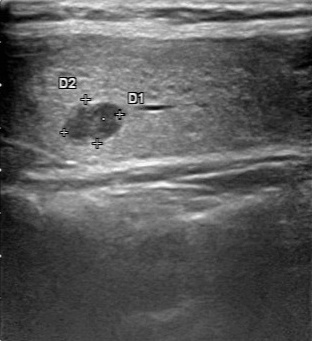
Still image from a thyroid ultrasound examination.
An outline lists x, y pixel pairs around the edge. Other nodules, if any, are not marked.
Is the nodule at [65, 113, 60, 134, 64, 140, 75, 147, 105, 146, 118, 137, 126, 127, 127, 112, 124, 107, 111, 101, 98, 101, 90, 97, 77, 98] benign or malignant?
Malignant.